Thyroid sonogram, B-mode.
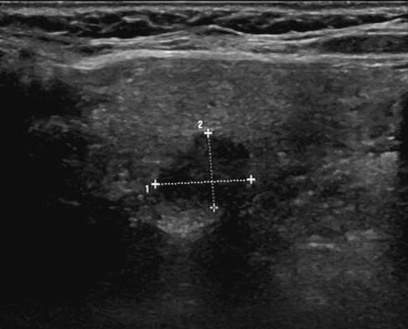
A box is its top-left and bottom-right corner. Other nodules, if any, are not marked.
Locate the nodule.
(154, 131), (252, 212)
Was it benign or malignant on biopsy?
Benign.